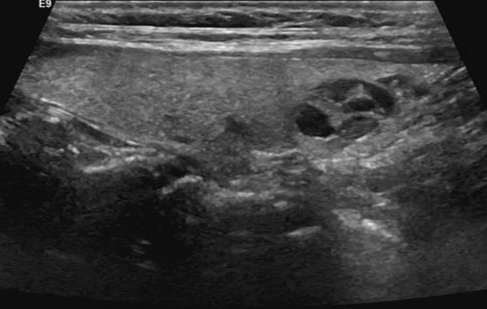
B-mode ultrasound of the thyroid.
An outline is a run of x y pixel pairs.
Benign nodule (needle biopsy): 424 76 405 70 375 80 338 74 325 76 297 104 292 116 292 126 301 135 334 145 348 145 391 122 401 111 421 99 431 89.